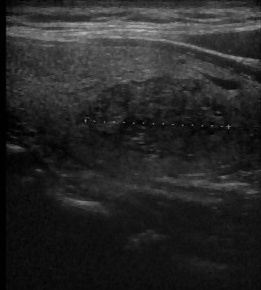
Grey-scale thyroid ultrasound image.
Calipers are visible.
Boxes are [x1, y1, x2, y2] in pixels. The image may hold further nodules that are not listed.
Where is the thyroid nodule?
[76, 71, 249, 165]
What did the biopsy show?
Biopsy result: benign.